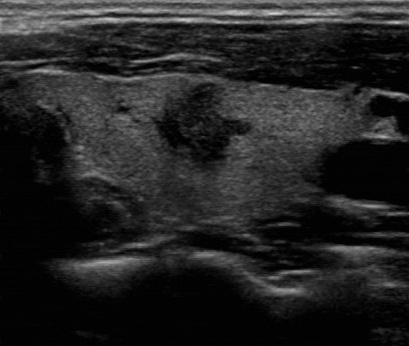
Neck ultrasound showing the thyroid, grey scale.
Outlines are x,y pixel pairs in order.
The nodule is at [200,80,183,95,166,101,150,122,161,140,182,159,204,167,226,164,235,138,256,126,235,118,224,110,227,86,217,81]. It was malignant on biopsy.